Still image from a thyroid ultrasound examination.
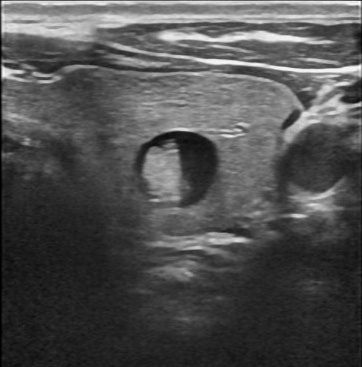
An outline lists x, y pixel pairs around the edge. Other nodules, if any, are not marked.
{"nodules": [{"outline": [136, 146, 132, 161, 133, 172, 145, 197, 157, 199, 174, 207, 208, 201, 222, 164, 220, 147, 213, 135, 195, 130, 164, 130, 156, 132]}], "biopsy": "malignant"}